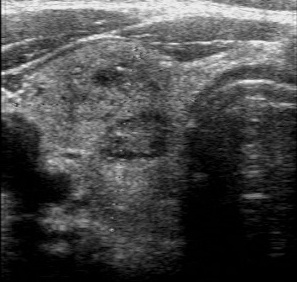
Neck ultrasound showing the thyroid, grey scale.
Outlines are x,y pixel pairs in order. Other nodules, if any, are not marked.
Ultrasound: A focal thyroid nodule is seen at [67,50,57,66,49,103,46,137,51,150,63,158,132,167,169,158,197,99,196,79,187,64,135,40,115,36].
Biopsy: benign.